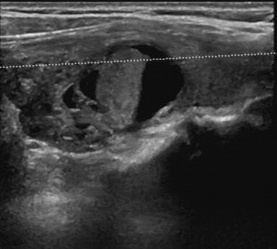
Grey-scale thyroid ultrasound image.
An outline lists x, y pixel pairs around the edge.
A focal thyroid nodule is seen at [187, 73, 177, 57, 158, 42, 119, 41, 81, 56, 36, 58, 13, 67, 6, 99, 17, 117, 16, 126, 30, 140, 65, 151, 89, 151, 127, 142, 167, 120, 187, 85]. It spans about two thirds of the image width. Benign on needle biopsy.